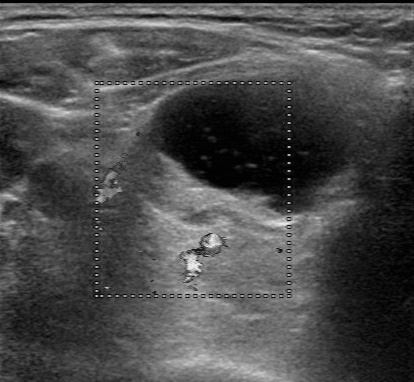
Ultrasound image of the thyroid gland.
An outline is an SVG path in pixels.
Nodule: M155 111L150 142L158 156L208 189L260 197L282 215L325 206L343 190L352 172L342 104L330 85L307 70L251 69L206 76L175 92Z
Biopsy result: benign